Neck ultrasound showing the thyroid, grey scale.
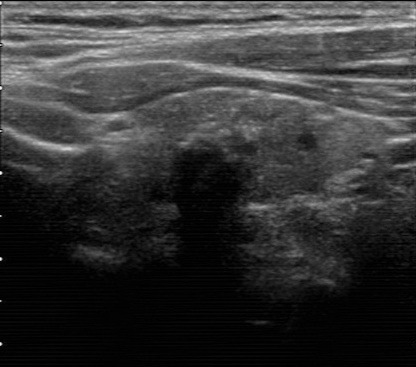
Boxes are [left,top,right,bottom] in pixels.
Location: [169,105,310,205]
Cytology: malignant